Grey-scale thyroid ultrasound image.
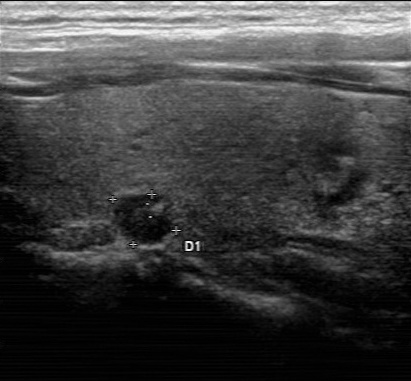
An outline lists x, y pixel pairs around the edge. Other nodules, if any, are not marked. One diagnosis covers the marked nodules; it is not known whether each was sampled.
Two nodules are marked, from left to right: [169, 195, 155, 191, 125, 192, 113, 198, 105, 213, 114, 231, 130, 251, 152, 252, 167, 249, 175, 239, 181, 223, 180, 210, 176, 201]; [342, 131, 324, 132, 311, 152, 307, 190, 310, 210, 316, 224, 333, 226, 340, 223, 340, 209, 364, 197, 371, 166, 358, 136]. One diagnosis is recorded for this image: malignant.